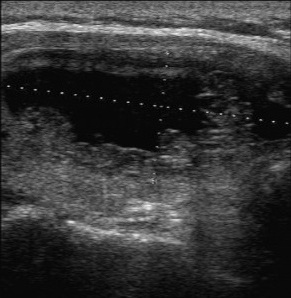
Neck ultrasound showing the thyroid, grey scale.
The image carries calipers.
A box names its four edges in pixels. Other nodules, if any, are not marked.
Finding: A focal thyroid nodule is seen at left=0, top=41, right=291, bottom=187.
Biopsy outcome: benign.